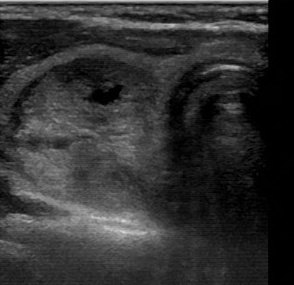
B-mode thyroid ultrasound.
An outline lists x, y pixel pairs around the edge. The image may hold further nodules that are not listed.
{"nodules": [{"outline": [117, 57, 85, 53, 61, 59, 28, 82, 8, 108, 5, 157, 33, 190, 71, 211, 115, 205, 143, 180, 153, 161, 159, 110, 154, 83, 137, 67]}], "biopsy": "benign"}